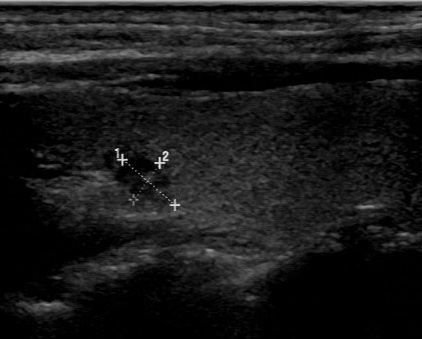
B-mode thyroid ultrasound.
Calipers have been placed.
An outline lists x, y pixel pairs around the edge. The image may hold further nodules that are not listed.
Biopsy-proven benign nodule at [99, 152, 104, 170, 119, 196, 145, 206, 158, 206, 173, 201, 177, 192, 177, 176, 169, 161, 159, 152, 149, 147, 135, 145, 108, 146].